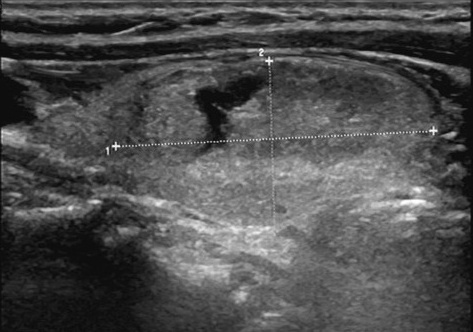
Thyroid sonogram, B-mode.
The image carries calipers.
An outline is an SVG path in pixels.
Benign nodule (needle biopsy): M124 122L129 159L148 173L218 188L290 189L377 179L401 164L420 96L389 69L320 56L229 58L191 65L153 83Z. Its width is about three fifths of the image's.